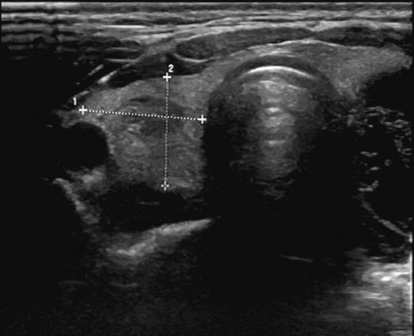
Neck ultrasound showing the thyroid, grey scale.
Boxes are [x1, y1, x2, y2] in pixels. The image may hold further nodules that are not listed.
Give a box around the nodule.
[109, 95, 186, 138]
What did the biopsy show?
Benign on needle biopsy.